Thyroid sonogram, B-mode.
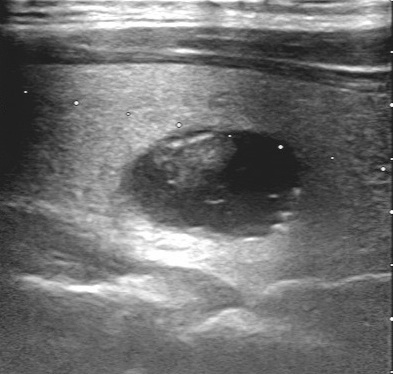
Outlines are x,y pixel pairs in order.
A focal thyroid nodule is seen at [124,185,136,212,195,235,255,239,282,232,306,210,310,176,306,157,290,142,257,129,200,124,177,129,151,142,130,162]. Biopsy result: benign.